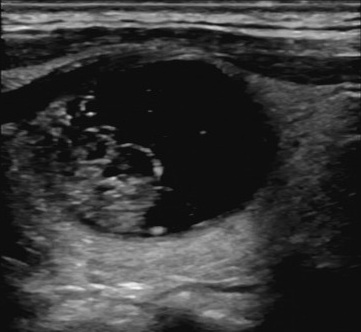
Grey-scale thyroid ultrasound image.
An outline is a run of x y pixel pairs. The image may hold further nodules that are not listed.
nodule: 17 94 16 125 40 190 63 211 111 234 154 238 220 223 250 202 276 155 270 113 240 79 202 57 86 60 44 73
biopsy: benign